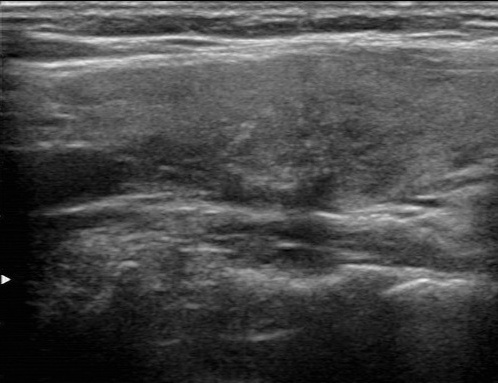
Still image from a thyroid ultrasound examination.
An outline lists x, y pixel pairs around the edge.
Finding: There is a thyroid nodule at [216, 117, 214, 129, 207, 134, 208, 166, 216, 181, 217, 198, 263, 214, 281, 213, 297, 218, 322, 209, 344, 184, 347, 164, 336, 147, 341, 115, 326, 102, 312, 95, 268, 95].
Biopsy outcome: malignant.